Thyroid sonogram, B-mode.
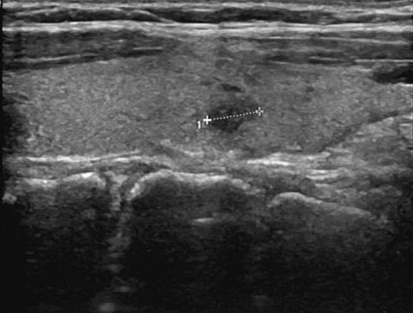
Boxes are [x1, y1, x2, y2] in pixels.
Nodule: [207, 93, 263, 134]
Biopsy result: benign